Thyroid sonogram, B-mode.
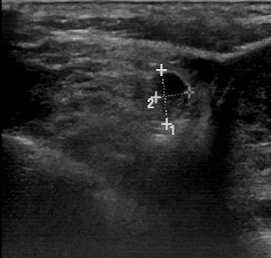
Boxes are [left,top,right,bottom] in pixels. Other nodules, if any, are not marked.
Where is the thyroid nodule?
[15,53,190,143]
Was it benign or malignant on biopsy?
Benign.